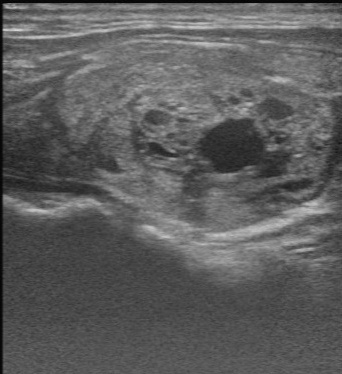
Thyroid sonogram, B-mode.
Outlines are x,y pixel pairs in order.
Benign nodule (needle biopsy): [87,138,88,177,180,227,226,227,287,208,324,190,336,153,332,100,264,71,163,70,124,87,100,112]. Its width is about three quarters of the image's.